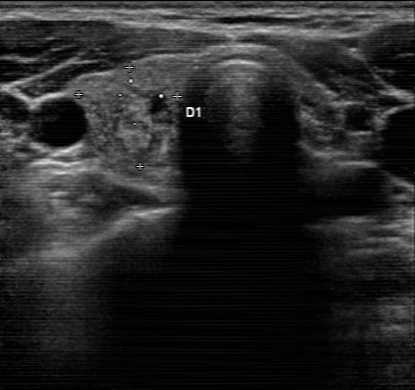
Still image from a thyroid ultrasound examination.
Calipers are visible.
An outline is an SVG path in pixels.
Thyroid nodule: M97 97L92 110L98 134L99 152L113 159L136 164L151 165L162 160L167 144L176 128L178 118L163 94L132 89L114 91Z. It was malignant on biopsy.